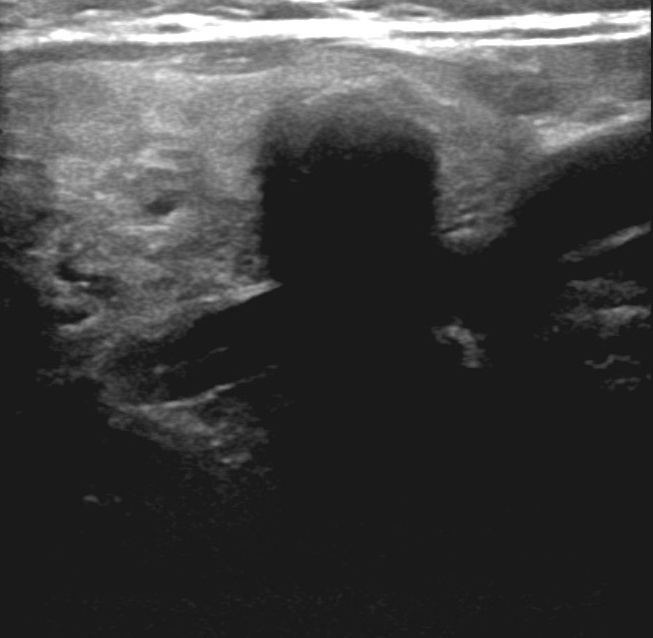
Grey-scale thyroid ultrasound image.
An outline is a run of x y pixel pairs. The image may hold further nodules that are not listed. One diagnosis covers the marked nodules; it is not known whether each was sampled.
Location 1: 209 159 196 145 187 140 151 138 127 144 107 157 95 171 90 187 95 207 110 221 125 225 182 216 204 201 209 181
Location 2: 259 116 255 165 260 184 296 204 339 212 426 204 443 183 446 153 436 113 422 96 387 82 301 82 276 94
Diagnosis: benign (for the image as a whole)